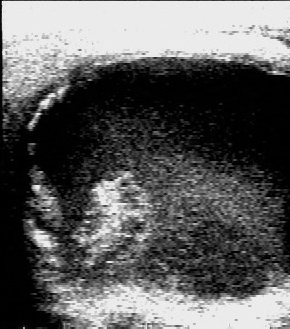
Grey-scale thyroid ultrasound image.
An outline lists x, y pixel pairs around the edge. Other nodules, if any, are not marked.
{"nodules": [{"outline": [23, 105, 14, 152, 20, 232, 38, 263, 82, 295, 145, 284, 189, 297, 251, 296, 288, 272, 287, 69, 249, 54, 103, 55, 48, 82]}], "biopsy": "benign"}